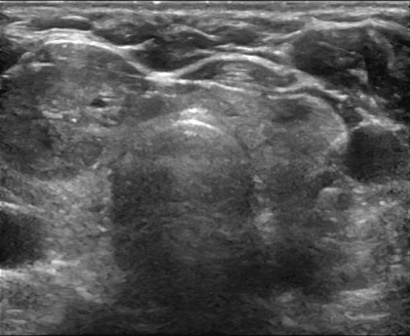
Neck ultrasound showing the thyroid, grey scale.
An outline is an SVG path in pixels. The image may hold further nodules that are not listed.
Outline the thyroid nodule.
M0 163L44 183L70 180L105 159L124 125L197 102L194 94L210 86L142 80L90 66L12 67L0 76Z
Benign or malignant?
Malignant.